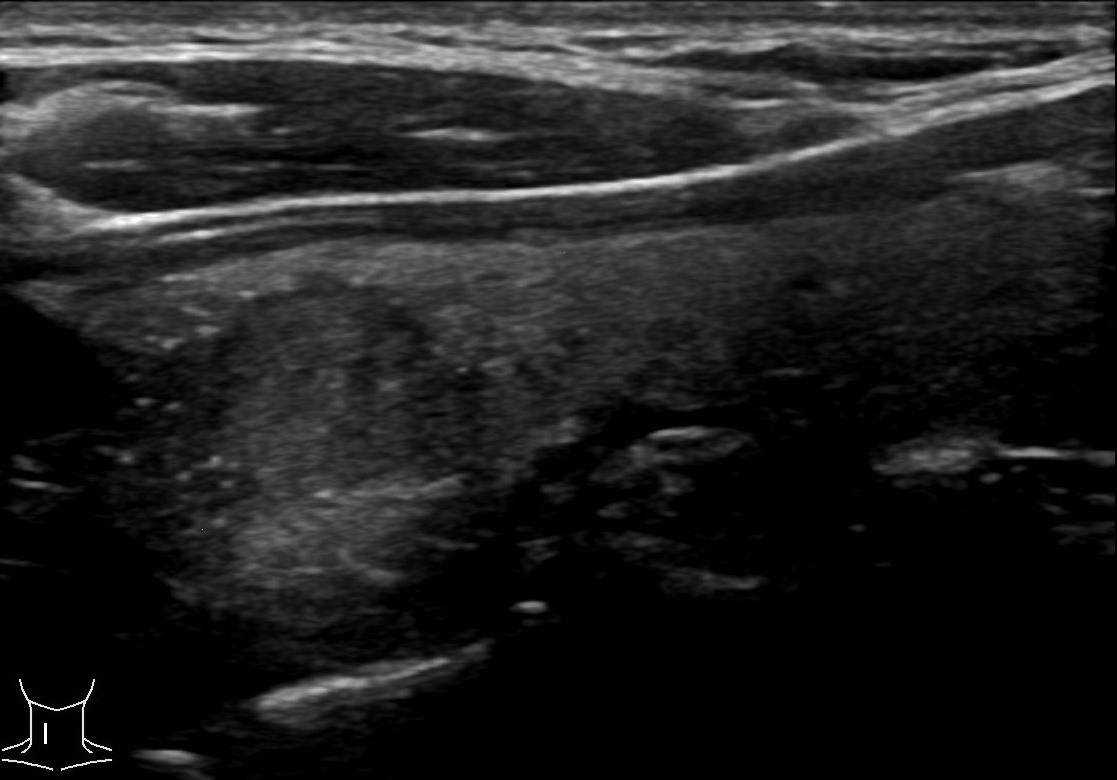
B-mode thyroid ultrasound.
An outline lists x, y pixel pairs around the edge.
Ultrasound: The nodule is at [333, 269, 297, 269, 285, 285, 246, 293, 203, 290, 144, 325, 98, 459, 118, 543, 178, 604, 274, 631, 332, 629, 452, 566, 475, 534, 488, 442, 484, 377, 429, 301].
Biopsy: malignant.